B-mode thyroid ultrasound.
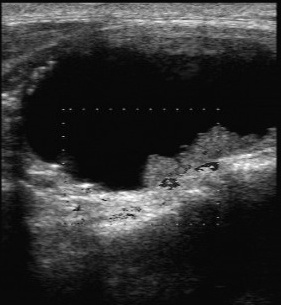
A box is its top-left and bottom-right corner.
Findings: There is a thyroid nodule at (12, 34), (273, 191).
Cytology: benign.